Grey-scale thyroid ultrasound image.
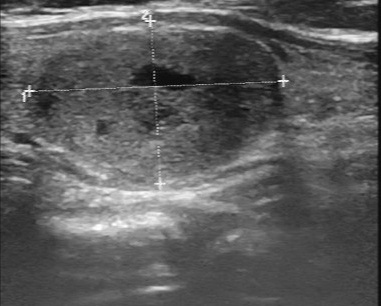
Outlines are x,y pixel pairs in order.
Biopsy-proven benign nodule at [279,70,266,46,247,30,225,22,167,17,74,27,32,42,22,91,36,133,68,161,122,182,181,181,223,168,265,141,277,121].